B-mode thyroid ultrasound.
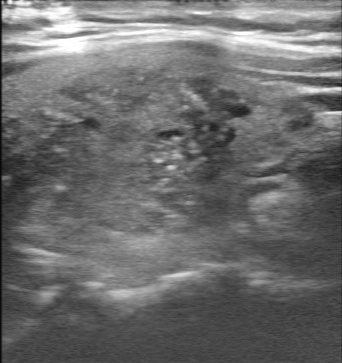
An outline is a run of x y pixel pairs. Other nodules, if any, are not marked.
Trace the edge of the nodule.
342 110 280 75 189 55 92 70 4 111 1 230 62 247 144 243 239 225 269 237 296 232 318 206 342 196
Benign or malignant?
Malignant.